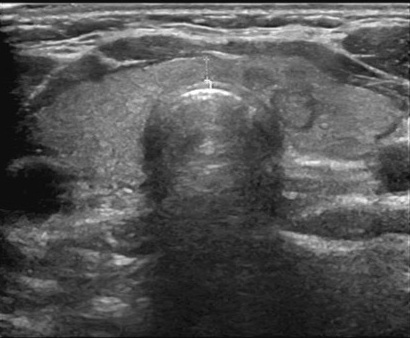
B-mode ultrasound of the thyroid.
Calipers are visible.
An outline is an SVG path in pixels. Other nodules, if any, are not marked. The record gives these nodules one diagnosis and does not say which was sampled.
Ultrasound: A lobed area that may be several touching nodules is marked at M236 74L246 84L258 89L273 85L267 96V108L288 127L299 132L311 127L318 110L312 93V67L294 60L276 70L267 71L254 64Z.
Diagnosis: malignant, recorded for the image as a whole.